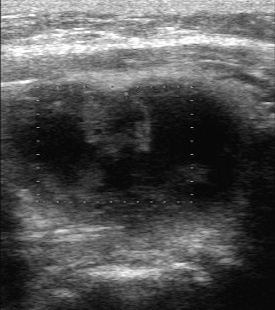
Still image from a thyroid ultrasound examination.
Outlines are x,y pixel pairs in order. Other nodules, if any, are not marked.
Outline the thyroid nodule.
[18,87,7,117,5,151,16,195,34,211,86,228,154,234,219,220,231,207,246,171,248,146,232,110,213,90,159,84,138,95,107,95,89,77,39,78]
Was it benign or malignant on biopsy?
Needle biopsy: benign.